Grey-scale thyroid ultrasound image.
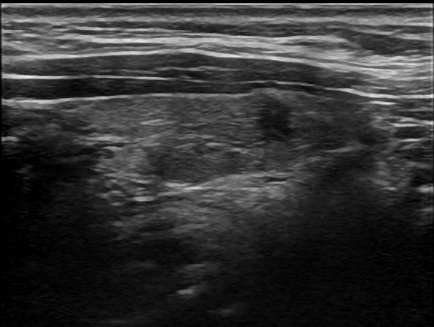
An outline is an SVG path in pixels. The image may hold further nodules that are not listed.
A small thyroid nodule at M264 95L257 103L256 127L260 135L268 141L281 140L287 135L289 126L286 107L275 96L270 94Z, recorded as malignant.